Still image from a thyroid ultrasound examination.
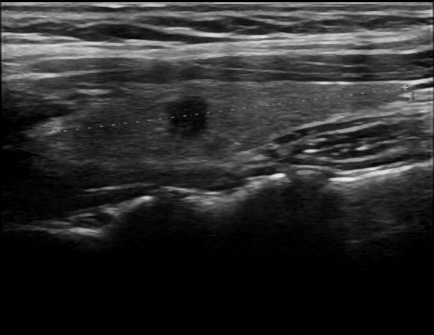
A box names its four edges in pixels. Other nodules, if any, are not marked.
A focal thyroid nodule is seen at left=162, top=94, right=209, bottom=140. It spans about a tenth of the image width. Cytology from needle biopsy was malignant.